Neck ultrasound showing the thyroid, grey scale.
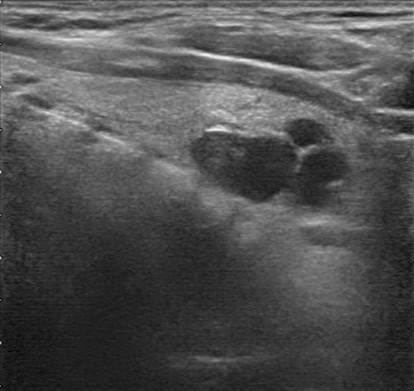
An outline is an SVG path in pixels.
A thyroid nodule, benign on biopsy, at M193 122L185 136V153L199 178L242 201L286 208L333 210L343 201L354 173L341 141L319 120L275 104L251 102L212 111Z. Its width is about two fifths of the image's.